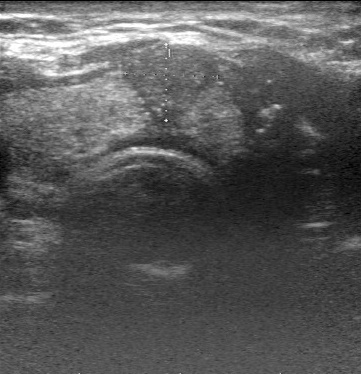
Thyroid sonogram, B-mode.
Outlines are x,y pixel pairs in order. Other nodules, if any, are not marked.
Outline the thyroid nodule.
[129,61,124,72,125,85,142,112,156,119,183,122,200,119,212,111,224,76,222,61,213,51,185,43,159,43,137,54]
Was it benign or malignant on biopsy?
Malignant.